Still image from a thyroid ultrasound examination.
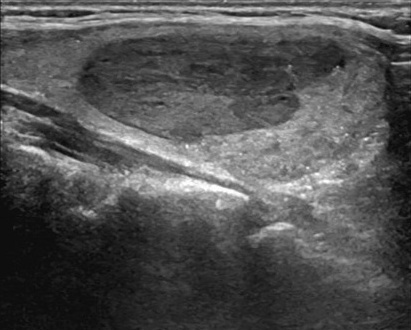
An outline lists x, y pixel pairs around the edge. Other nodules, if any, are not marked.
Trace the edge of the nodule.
[348, 62, 342, 48, 327, 39, 275, 33, 152, 35, 97, 44, 80, 61, 76, 81, 88, 104, 139, 130, 174, 139, 231, 136, 287, 120, 337, 83]
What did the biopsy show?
Biopsy result: benign.